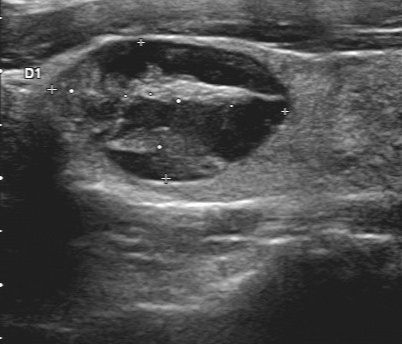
B-mode thyroid ultrasound.
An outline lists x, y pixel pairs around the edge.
Malignant nodule (needle biopsy): [42, 92, 57, 123, 84, 154, 113, 172, 155, 183, 214, 180, 244, 169, 274, 139, 297, 102, 295, 88, 261, 56, 146, 37, 108, 37, 82, 50, 49, 75].